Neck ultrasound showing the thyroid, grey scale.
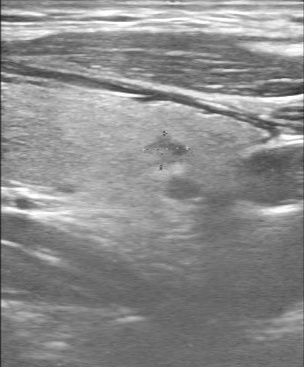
Calipers have been placed.
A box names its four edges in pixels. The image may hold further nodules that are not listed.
Location: left=141, top=129, right=193, bottom=170
Cytology: benign